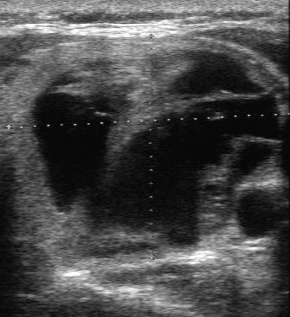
Neck ultrasound showing the thyroid, grey scale.
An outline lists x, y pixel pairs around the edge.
Ultrasound: Thyroid nodule: [269, 88, 242, 65, 214, 55, 85, 59, 69, 68, 30, 108, 39, 183, 60, 232, 81, 248, 119, 254, 190, 245, 226, 223, 235, 190, 275, 148, 279, 106].
Biopsy: benign.